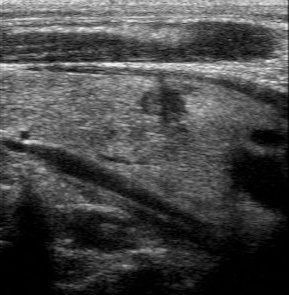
Thyroid sonogram, B-mode.
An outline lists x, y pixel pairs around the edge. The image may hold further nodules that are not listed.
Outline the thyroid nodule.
[149, 77, 137, 98, 132, 102, 130, 107, 131, 111, 154, 126, 161, 137, 167, 140, 190, 135, 190, 107, 188, 99, 200, 91, 202, 86, 166, 73, 157, 73]
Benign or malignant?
It was malignant on biopsy.